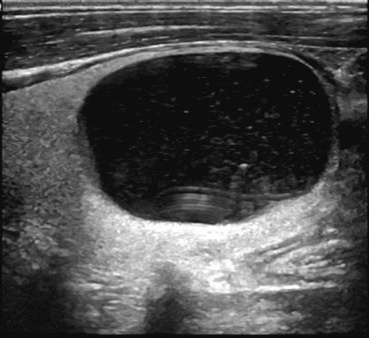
B-mode ultrasound of the thyroid.
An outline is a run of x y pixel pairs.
There is a thyroid nodule at 83 105 78 131 92 180 122 211 150 221 223 224 243 219 308 188 324 166 331 142 326 91 303 63 282 56 193 53 154 59 110 74. Its width is about two thirds of the image's. Benign on needle biopsy.